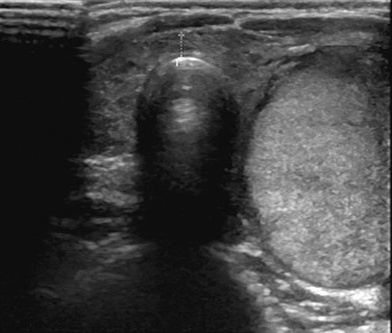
B-mode ultrasound of the thyroid.
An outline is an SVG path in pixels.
Nodule: M383 39L312 43L284 54L270 70L244 131L240 192L256 253L277 273L317 290L364 293L390 280L391 47Z
Biopsy result: benign